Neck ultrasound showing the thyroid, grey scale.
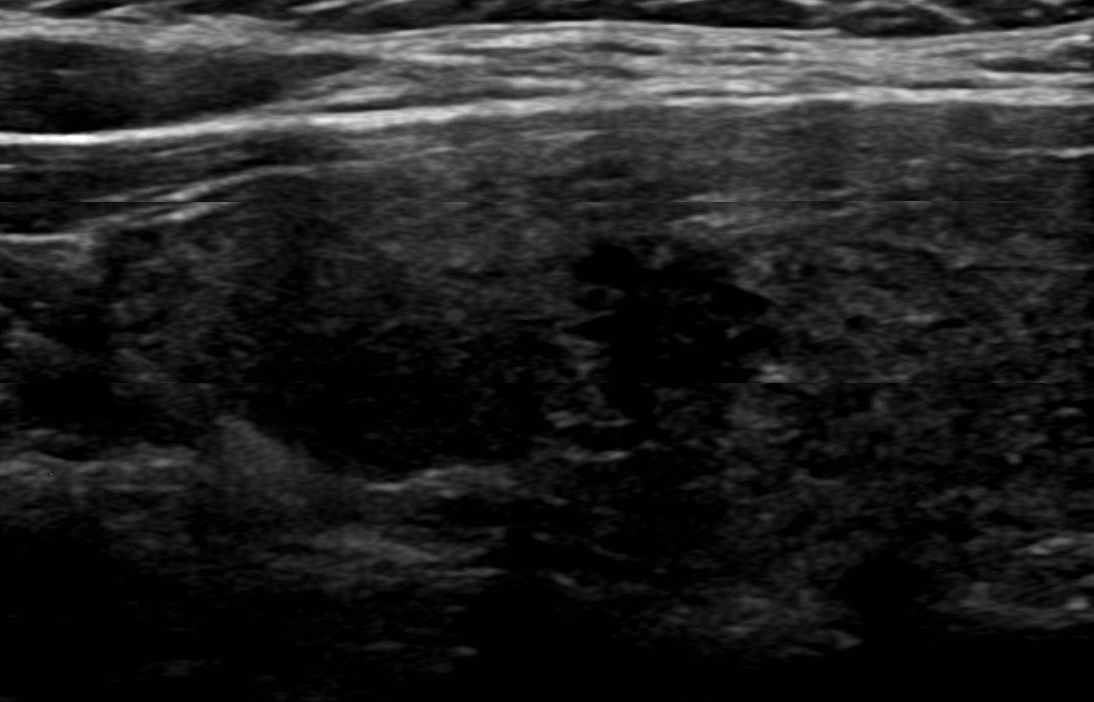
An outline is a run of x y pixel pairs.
Biopsy-proven malignant nodule at 560 236 544 316 591 418 676 454 717 454 736 438 756 383 786 355 781 300 757 260 724 238 689 230 635 235 581 229.